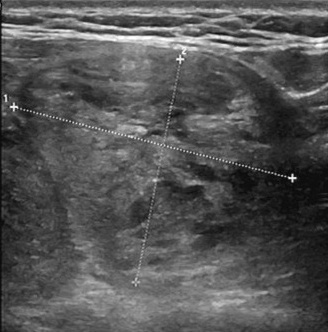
Grey-scale thyroid ultrasound image.
Calipers have been placed.
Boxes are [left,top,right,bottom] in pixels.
Finding: Thyroid nodule: [12,51,307,284].
Biopsy outcome: benign.